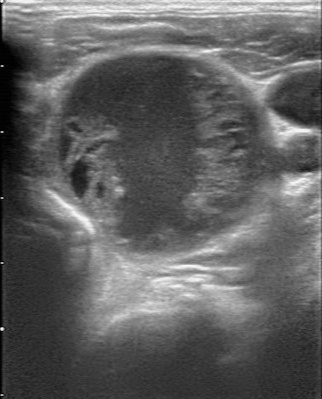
B-mode thyroid ultrasound.
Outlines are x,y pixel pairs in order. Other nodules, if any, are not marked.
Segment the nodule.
[91,63,54,98,41,124,37,169,43,180,127,253,179,253,244,222,260,191,262,142,254,105,238,81,214,63,183,54,132,53]
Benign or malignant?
It was benign on biopsy.